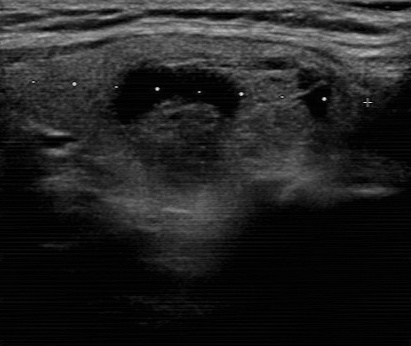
Thyroid sonogram, B-mode.
The image carries calipers.
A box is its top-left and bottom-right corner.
The nodule is at (110, 63), (241, 179). Cytology from needle biopsy was benign.